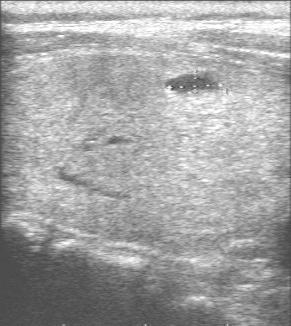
Thyroid sonogram, B-mode.
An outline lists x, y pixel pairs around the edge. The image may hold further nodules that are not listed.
{"nodules": [{"outline": [161, 79, 161, 85, 167, 91, 174, 94, 197, 94, 216, 91, 220, 82, 216, 76, 203, 71, 181, 71]}], "biopsy": "benign"}